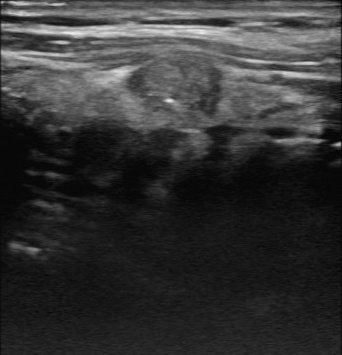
Grey-scale thyroid ultrasound image.
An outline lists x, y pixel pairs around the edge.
Biopsy-proven malignant nodule at [226, 75, 224, 68, 219, 67, 215, 59, 204, 52, 190, 50, 151, 57, 135, 65, 113, 85, 137, 102, 144, 116, 158, 116, 167, 126, 189, 129, 197, 128, 216, 118, 226, 93].